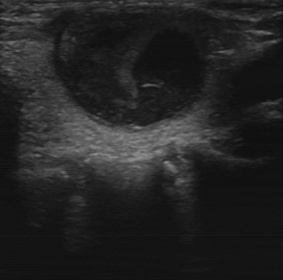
Neck ultrasound showing the thyroid, grey scale.
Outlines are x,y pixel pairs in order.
There is a thyroid nodule at [38,26,37,35,69,105,84,122,110,132,154,131,186,119,199,108,223,71,222,32,218,19,208,9,82,7,58,12]. Needle biopsy: benign.